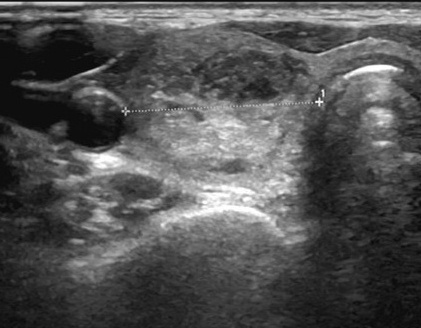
B-mode ultrasound of the thyroid.
Calipers are visible.
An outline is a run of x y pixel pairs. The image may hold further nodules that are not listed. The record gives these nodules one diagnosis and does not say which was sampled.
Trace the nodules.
One lobed outline is marked, which may hold touching nodules: 317 89 304 65 273 48 235 45 209 55 159 50 142 65 128 106 136 117 202 124 209 118 237 117 267 126 300 117 313 106.
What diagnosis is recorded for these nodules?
One diagnosis is recorded for this image: benign.